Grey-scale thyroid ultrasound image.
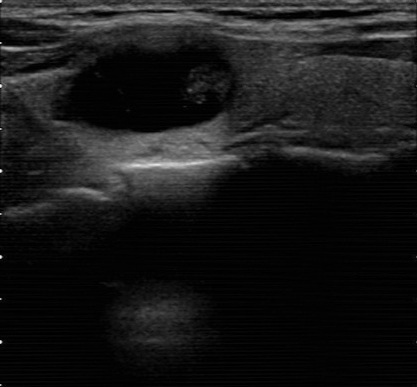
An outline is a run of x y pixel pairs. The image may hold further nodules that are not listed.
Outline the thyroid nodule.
244 78 238 57 215 36 174 34 102 47 63 73 52 87 50 107 61 120 105 133 136 137 170 135 229 111 242 93
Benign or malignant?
Biopsy result: benign.